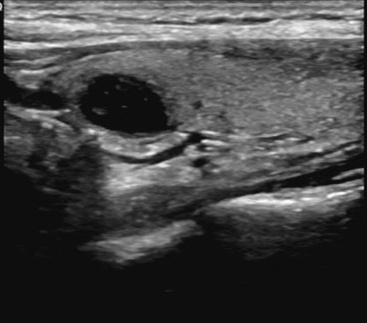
Grey-scale thyroid ultrasound image.
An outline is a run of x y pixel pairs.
Finding: Thyroid nodule: 76 87 74 102 80 121 107 138 157 135 171 130 175 122 171 91 157 78 139 70 92 70. It spans about a quarter of the image width.
Biopsy outcome: benign.